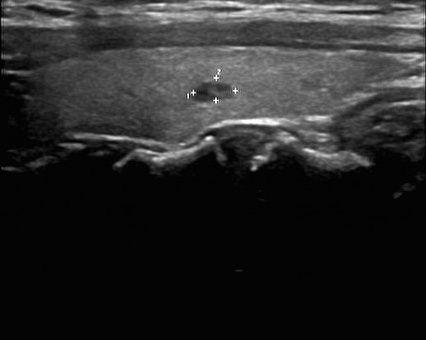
B-mode ultrasound of the thyroid.
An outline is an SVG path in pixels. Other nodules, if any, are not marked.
Finding: There is a thyroid nodule at M235 89L230 83L221 80H214L199 83L192 89L190 95L194 101L200 104L218 103L230 100L236 97Z.
Diagnosis on record: malignant.